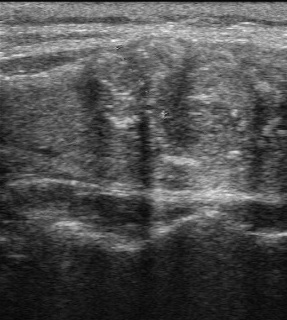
B-mode ultrasound of the thyroid.
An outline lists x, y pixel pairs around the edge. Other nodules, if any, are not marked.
There are two marked nodules (left to right): [89, 58, 80, 69, 76, 83, 76, 95, 85, 114, 97, 126, 108, 131, 137, 133, 147, 125, 153, 109, 153, 77, 150, 70, 141, 59, 120, 52, 109, 51]; [186, 50, 161, 73, 156, 86, 155, 114, 163, 138, 182, 152, 205, 157, 249, 148, 258, 141, 270, 121, 270, 112, 258, 83, 223, 49, 194, 47].